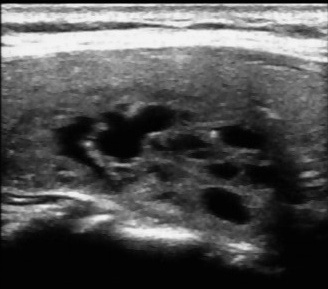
Grey-scale thyroid ultrasound image.
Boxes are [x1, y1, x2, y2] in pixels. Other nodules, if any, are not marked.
Finding: There is a thyroid nodule at [1, 84, 275, 248].
Biopsy outcome: benign.